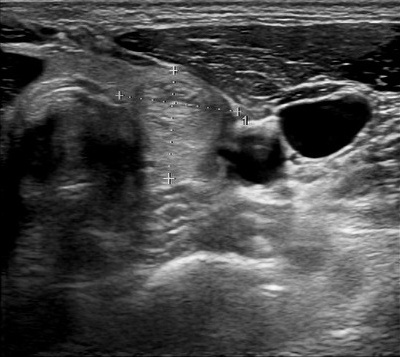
Grey-scale thyroid ultrasound image.
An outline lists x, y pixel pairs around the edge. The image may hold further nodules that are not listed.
{"nodules": [{"outline": [133, 85, 130, 105, 147, 135, 165, 145, 189, 149, 212, 147, 219, 140, 224, 128, 226, 108, 220, 96, 205, 83, 192, 78, 167, 75, 142, 80]}], "biopsy": "benign"}